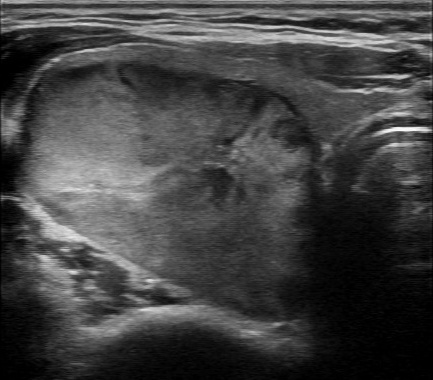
Still image from a thyroid ultrasound examination.
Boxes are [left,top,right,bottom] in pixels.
A nodule is marked at [12,60,319,323]. Its width is about three quarters of the image's. Benign on needle biopsy.